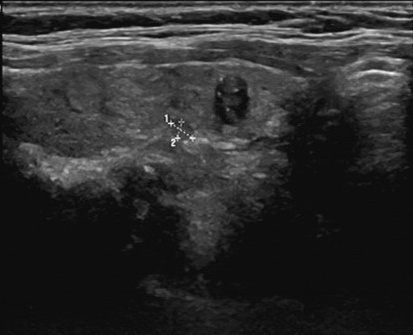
Thyroid sonogram, B-mode.
Calipers are visible.
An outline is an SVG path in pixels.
Finding: A nodule is marked at M223 73L216 79L213 85V101L211 111L215 119L220 123L230 127L240 128L250 118L251 89L248 80L238 69Z.
Biopsy outcome: malignant.